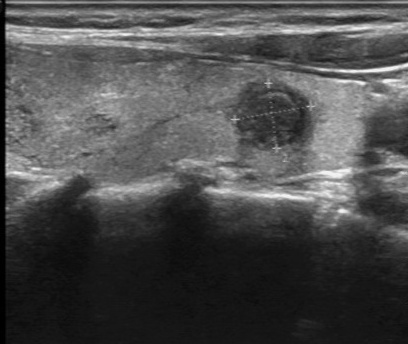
Grey-scale thyroid ultrasound image.
Calipers are visible.
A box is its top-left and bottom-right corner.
A nodule is marked at (226, 77), (317, 156). Cytology from needle biopsy was benign.